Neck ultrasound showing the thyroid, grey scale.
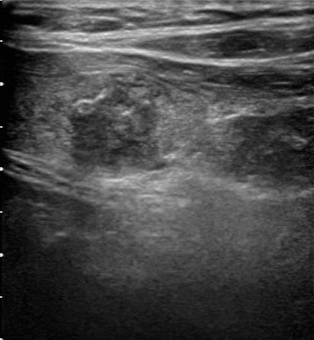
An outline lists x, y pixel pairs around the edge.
Benign nodule (needle biopsy): [77, 91, 66, 130, 66, 154, 76, 166, 106, 171, 156, 171, 167, 162, 170, 151, 171, 99, 166, 88, 144, 80, 110, 78].